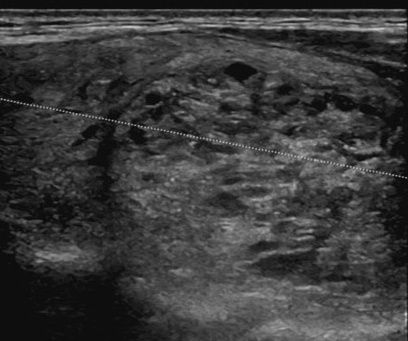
Still image from a thyroid ultrasound examination.
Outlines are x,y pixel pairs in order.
Ultrasound: A focal thyroid nodule is seen at [123,55,108,92,111,204,131,227,186,261,254,282,345,292,378,288,400,268,405,111,393,81,336,52,222,31,141,39]. It spans about three quarters of the image width.
Biopsy: benign.